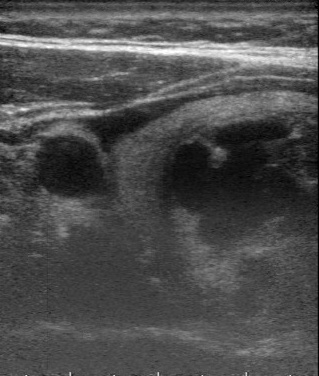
Neck ultrasound showing the thyroid, grey scale.
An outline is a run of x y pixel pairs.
Thyroid nodule: 316 116 295 110 235 114 186 123 163 136 152 164 152 206 170 250 182 262 205 268 296 272 318 262. Biopsy result: benign.